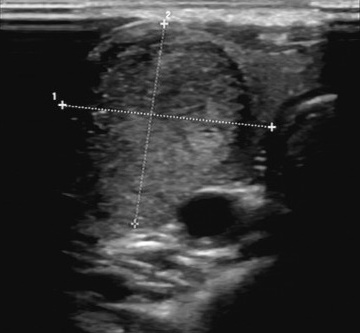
Neck ultrasound showing the thyroid, grey scale.
The image carries calipers.
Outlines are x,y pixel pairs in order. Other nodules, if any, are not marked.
Findings: Thyroid nodule: [250,55,175,20,137,20,81,51,61,87,54,146,56,187,76,233,98,240,152,233,176,222,203,189,236,190,268,181,274,105,266,73].
Cytology: malignant.